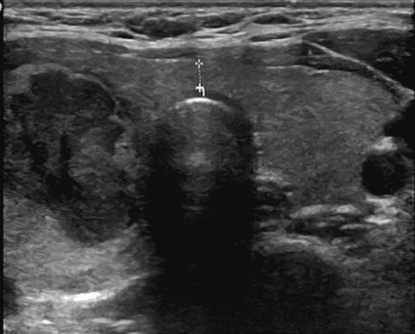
Grey-scale thyroid ultrasound image.
Calipers are visible.
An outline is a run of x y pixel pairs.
The nodule is at 9 67 0 75 0 194 45 210 63 236 78 244 95 247 113 241 142 216 144 140 135 116 115 90 90 75 43 61. Its width is about a third of the image's. Biopsy result: benign.